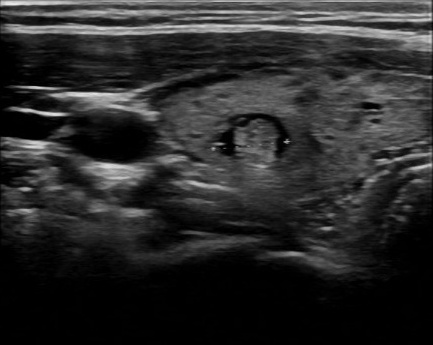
Thyroid sonogram, B-mode.
Calipers are visible.
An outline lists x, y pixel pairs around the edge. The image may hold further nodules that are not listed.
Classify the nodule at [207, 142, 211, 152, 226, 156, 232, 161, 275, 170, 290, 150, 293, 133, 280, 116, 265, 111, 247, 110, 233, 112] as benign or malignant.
Benign.